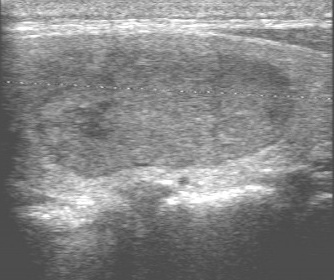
Neck ultrasound showing the thyroid, grey scale.
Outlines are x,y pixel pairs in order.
Biopsy-proven benign nodule at [22,58,20,93,31,123,61,165,88,178,139,168,217,168,283,141,303,118,301,77,292,62,244,42,67,35,32,41].